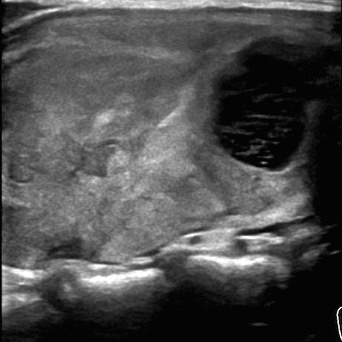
Thyroid sonogram, B-mode.
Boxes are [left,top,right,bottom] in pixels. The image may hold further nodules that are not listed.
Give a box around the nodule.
[210,34,336,171]
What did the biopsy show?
Benign.